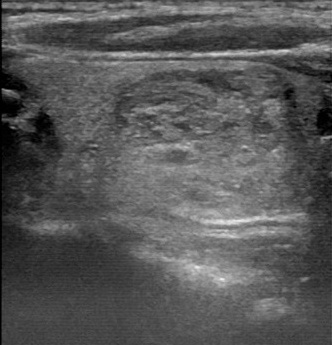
Neck ultrasound showing the thyroid, grey scale.
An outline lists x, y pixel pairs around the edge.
Location: [305, 127, 290, 78, 265, 64, 149, 72, 123, 83, 115, 103, 115, 119, 127, 152, 163, 166, 257, 168, 301, 140]
Cytology: benign